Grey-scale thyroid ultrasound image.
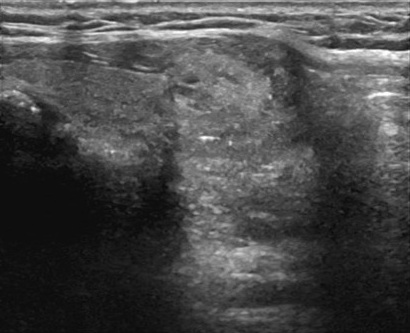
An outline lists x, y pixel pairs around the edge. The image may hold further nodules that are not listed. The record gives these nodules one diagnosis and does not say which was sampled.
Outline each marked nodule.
Two nodules are marked, from left to right: [0, 87, 0, 128, 3, 132, 16, 139, 52, 144, 71, 144, 78, 135, 74, 120, 65, 110, 50, 103, 41, 91, 19, 85]; [162, 71, 163, 97, 166, 104, 179, 115, 218, 123, 261, 121, 272, 113, 276, 96, 271, 76, 263, 68, 236, 54, 215, 52, 211, 46, 202, 47, 198, 54, 185, 55].
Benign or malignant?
One diagnosis is recorded for this image: malignant.